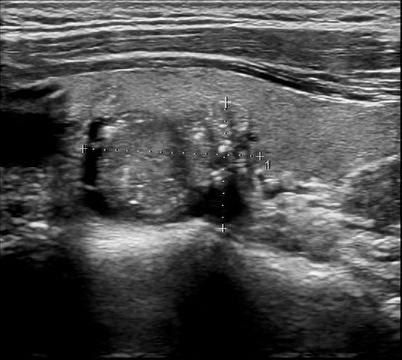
Grey-scale thyroid ultrasound image.
Calipers are visible.
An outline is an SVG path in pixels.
Biopsy-proven malignant nodule at M266 149L249 116L227 97L147 96L105 105L89 119L82 137L79 178L86 205L102 220L157 229L235 230L249 223L261 204Z.